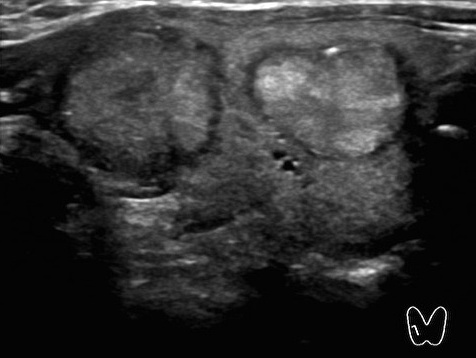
B-mode ultrasound of the thyroid.
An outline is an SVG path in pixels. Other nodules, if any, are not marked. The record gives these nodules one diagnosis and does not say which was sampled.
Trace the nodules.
Two nodules are marked, from left to right: M89 39L66 72L62 103L69 125L88 149L118 166L155 171L179 164L209 141L217 109L212 52L203 41L185 32L154 27H122Z; M383 45L353 39L331 46L317 58L286 52L269 54L253 70L254 95L298 145L330 159L370 158L397 132L405 102L398 66Z.
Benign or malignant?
The diagnosis recorded for this image is malignant.